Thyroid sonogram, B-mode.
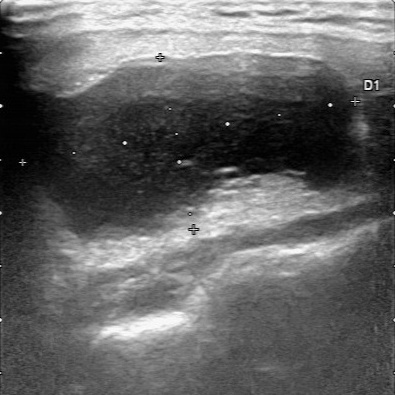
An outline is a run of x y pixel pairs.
Ultrasound: Thyroid nodule: 36 168 64 232 88 246 126 244 370 197 395 175 395 92 376 70 324 55 153 48 58 88 39 110.
Biopsy: benign.